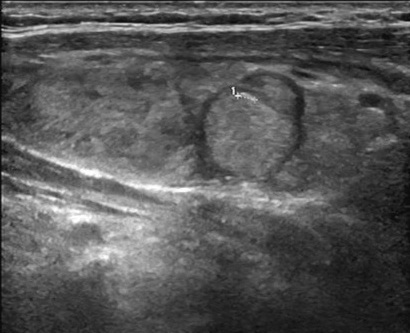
B-mode thyroid ultrasound.
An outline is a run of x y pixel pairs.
Location: 268 75 243 80 240 74 202 92 190 126 201 165 239 190 278 177 296 155 310 121 296 86
Cytology: benign